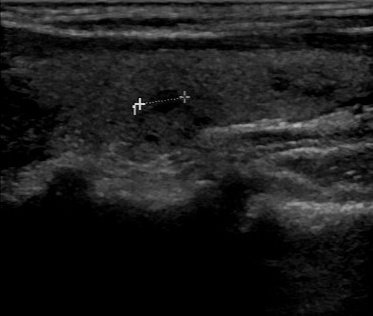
Still image from a thyroid ultrasound examination.
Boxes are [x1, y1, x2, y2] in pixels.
Location: [128, 82, 214, 153]
Cytology: benign